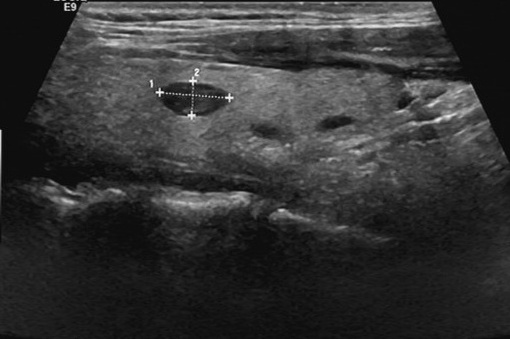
B-mode ultrasound of the thyroid.
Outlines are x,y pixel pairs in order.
Thyroid nodule: [160,92,162,102,171,113,181,116,210,116,220,111,228,104,227,94,218,87,207,84,186,82,167,84]. Benign on needle biopsy.